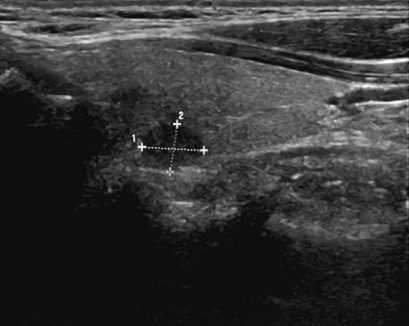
B-mode ultrasound of the thyroid.
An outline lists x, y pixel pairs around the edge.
Thyroid nodule: [165, 112, 159, 117, 154, 127, 138, 132, 136, 139, 143, 149, 146, 157, 155, 167, 163, 171, 183, 174, 181, 168, 194, 168, 202, 165, 204, 155, 210, 155, 210, 146, 203, 135, 187, 127, 192, 121, 191, 118, 178, 112]. It spans about a sixth of the image width. Biopsy result: malignant.